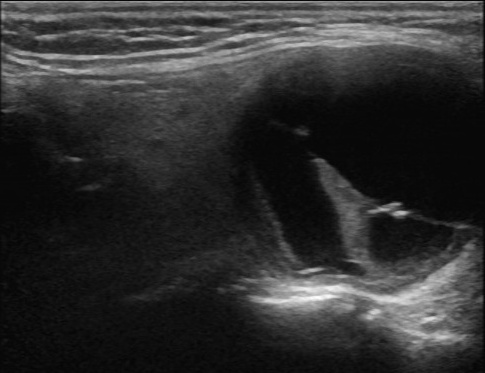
Still image from a thyroid ultrasound examination.
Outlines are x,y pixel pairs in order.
Finding: The nodule is at [259,81,235,114,229,140,257,181,291,256,314,272,361,285,422,274,456,251,465,236,485,230,485,105,473,82,420,61,310,64].
Biopsy outcome: benign.